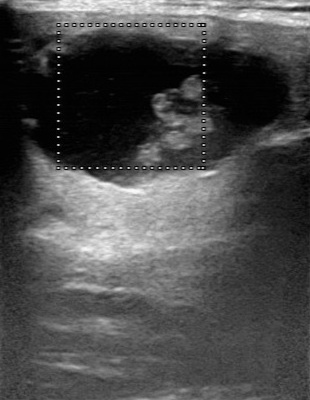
Thyroid ultrasound.
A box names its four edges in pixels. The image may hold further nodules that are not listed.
Ultrasound: The nodule is at left=5, top=22, right=295, bottom=192.
Biopsy: benign.